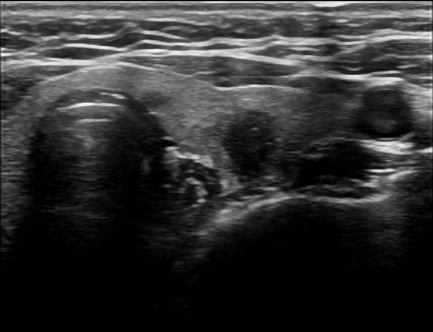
Thyroid sonogram, B-mode.
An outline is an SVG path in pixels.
Location: M239 108L232 117L221 139L227 162L232 171L240 180L251 183L269 176L271 165L277 154L278 141L284 130L276 119L261 110Z
Cytology: malignant